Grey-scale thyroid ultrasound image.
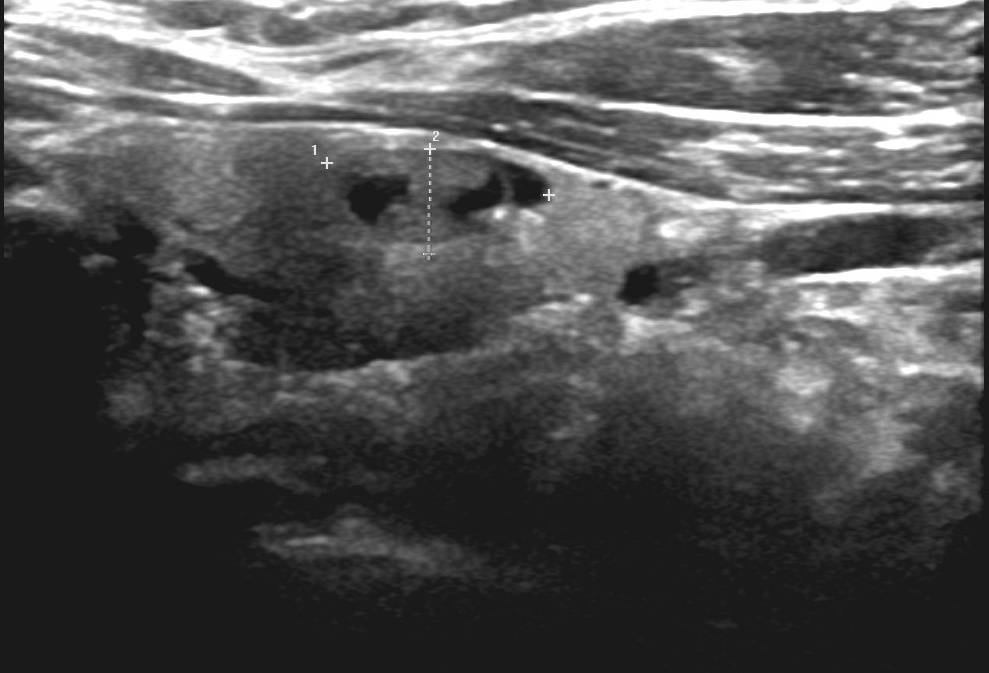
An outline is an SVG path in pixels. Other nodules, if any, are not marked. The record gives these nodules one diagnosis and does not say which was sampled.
Two nodules are marked, from left to right: M324 160L338 209L346 219L378 242L414 255L476 246L517 227L549 201V186L533 167L477 145L400 141L346 148Z; M711 274L705 260L695 254L669 253L645 258L629 265L621 275L618 284V299L633 309H665L687 301L706 283Z. One diagnosis is recorded for this image: benign.